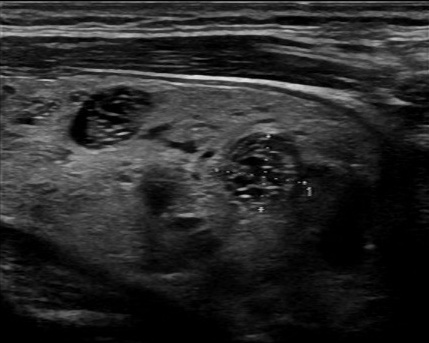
Thyroid sonogram, B-mode.
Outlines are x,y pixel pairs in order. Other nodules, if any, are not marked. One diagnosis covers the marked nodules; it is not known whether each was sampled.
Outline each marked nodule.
There are two marked nodules (left to right): [156,93,142,92,127,85,109,85,91,95,77,112,66,132,71,144,94,153,127,140,135,134,158,100]; [255,132,239,140,214,161,213,181,220,194,239,209,259,215,275,214,284,210,297,192,302,179,302,159,290,143,269,132].
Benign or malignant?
The diagnosis recorded for this image is benign.